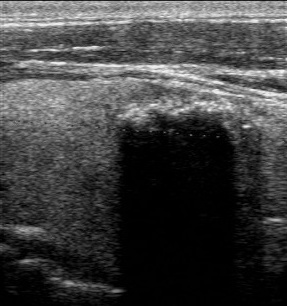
Neck ultrasound showing the thyroid, grey scale.
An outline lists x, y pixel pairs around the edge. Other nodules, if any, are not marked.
Malignant nodule (needle biopsy): [79, 99, 83, 110, 108, 127, 178, 140, 246, 135, 258, 131, 271, 116, 269, 107, 253, 98, 160, 79, 111, 80, 87, 90].